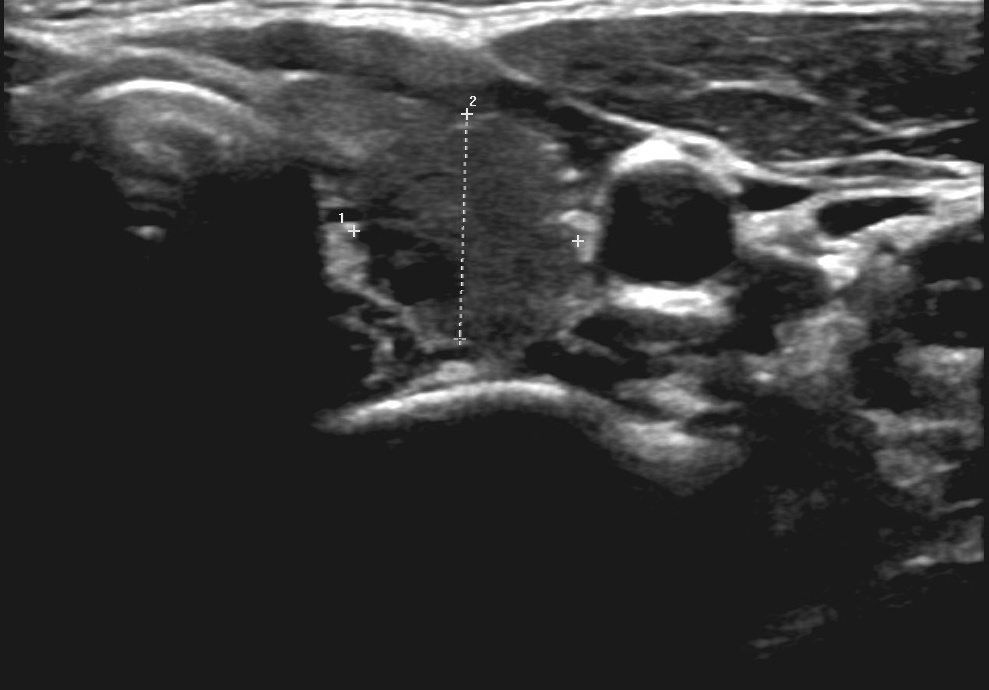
Grey-scale thyroid ultrasound image.
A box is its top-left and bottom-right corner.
A thyroid nodule, benign on biopsy, at (347, 106), (580, 340). It spans about a quarter of the image width.